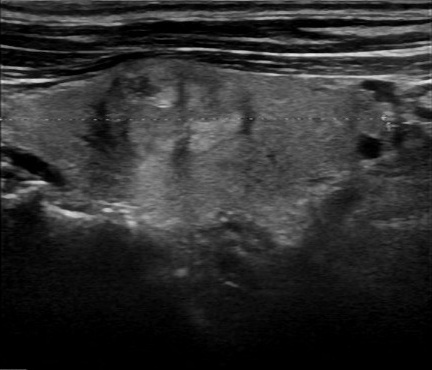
B-mode thyroid ultrasound.
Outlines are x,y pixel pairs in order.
nodule: [98,103,103,124,116,144,142,158,186,167,227,152,248,138,259,122,257,99,240,84,219,72,190,64,133,62,116,72,103,88]
biopsy: benign